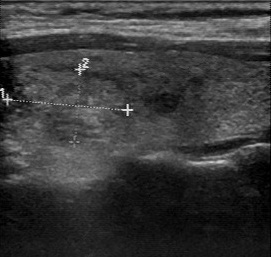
Grey-scale thyroid ultrasound image.
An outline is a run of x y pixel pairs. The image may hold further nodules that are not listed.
A nodule is marked at 6 87 6 102 14 113 60 143 82 145 109 142 120 135 127 123 128 95 119 82 103 73 80 67 43 66 28 69 14 76. Benign on needle biopsy.